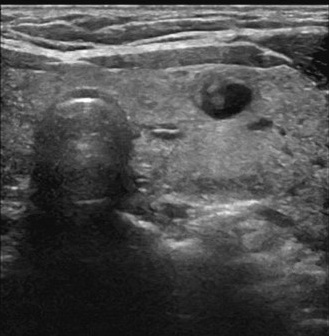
Grey-scale thyroid ultrasound image.
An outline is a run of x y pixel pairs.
Nodule: 260 73 250 67 234 63 202 67 195 74 188 88 186 99 198 111 212 120 233 121 254 112 260 98
Biopsy result: benign